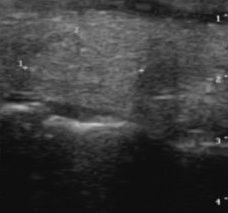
Still image from a thyroid ultrasound examination.
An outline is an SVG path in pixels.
Thyroid nodule: M23 56L24 72L34 95L45 102L71 108H108L126 101L140 90L148 67L144 60L128 54L113 43L69 31H48L36 37Z. Biopsy result: benign.